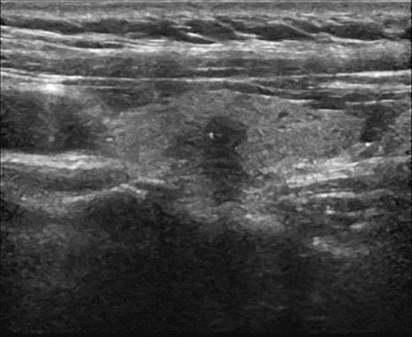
Grey-scale thyroid ultrasound image.
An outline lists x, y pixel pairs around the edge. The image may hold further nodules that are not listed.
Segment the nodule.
[231, 114, 214, 113, 196, 126, 178, 131, 159, 152, 164, 160, 184, 162, 196, 170, 199, 177, 210, 186, 212, 193, 204, 201, 213, 208, 225, 202, 241, 200, 248, 193, 278, 181, 262, 171, 250, 173, 241, 160, 237, 146, 250, 140, 246, 126]
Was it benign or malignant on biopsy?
Malignant.